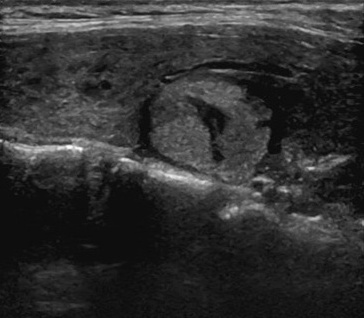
B-mode ultrasound of the thyroid.
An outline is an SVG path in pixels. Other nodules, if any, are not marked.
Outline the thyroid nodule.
M136 93L124 157L161 163L199 182L248 189L250 197L280 214L319 218L360 151L316 145L318 101L298 70L287 64L212 54L166 68Z
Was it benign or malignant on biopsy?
Needle biopsy: malignant.